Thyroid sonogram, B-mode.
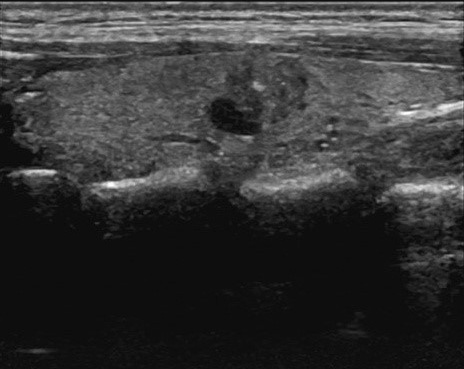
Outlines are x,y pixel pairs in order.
Nodule: [314,72,293,55,248,51,225,64,222,90,203,107,206,122,220,133,246,137,266,133,306,110]
Biopsy result: benign